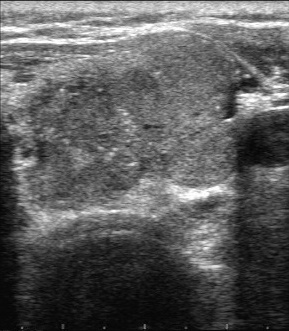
Neck ultrasound showing the thyroid, grey scale.
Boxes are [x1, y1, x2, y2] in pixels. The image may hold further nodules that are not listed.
{"nodules": [{"box": [4, 28, 267, 216]}], "biopsy": "malignant"}